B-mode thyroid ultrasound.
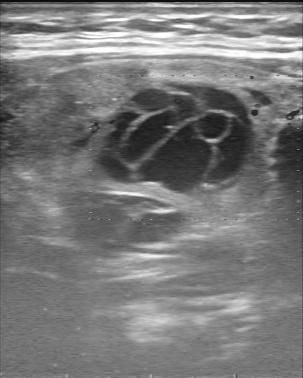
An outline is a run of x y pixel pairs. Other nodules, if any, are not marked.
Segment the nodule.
86 138 87 158 101 179 128 186 149 184 193 199 211 199 235 188 252 171 258 151 257 124 244 94 232 87 199 81 150 81 133 87 113 103
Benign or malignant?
Malignant.